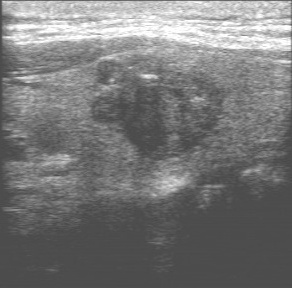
Thyroid sonogram, B-mode.
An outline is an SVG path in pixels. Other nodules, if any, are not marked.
Findings: The nodule is at M105 58L97 65L102 92L84 108L92 122L119 128L145 156L160 158L197 144L220 122L225 105L209 82L183 70H163L152 63V55L128 62Z.
Cytology: malignant.